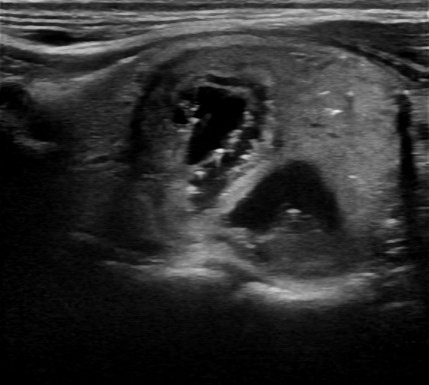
Still image from a thyroid ultrasound examination.
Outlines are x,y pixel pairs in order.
Nodule: [158,72,112,158,124,212,142,226,241,245,262,260,294,265,370,260,403,232,401,108,395,84,377,61,288,49,201,52]
Biopsy result: malignant